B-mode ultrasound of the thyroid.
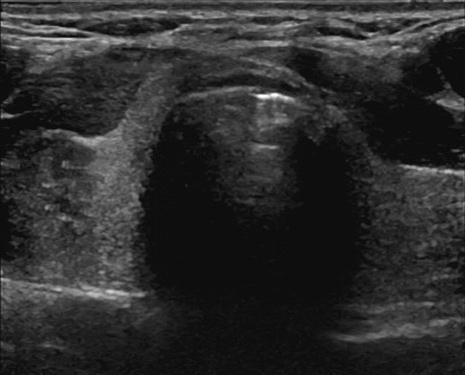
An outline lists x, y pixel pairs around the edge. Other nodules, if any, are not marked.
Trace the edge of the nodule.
[87, 138, 32, 138, 10, 149, 1, 161, 0, 254, 6, 264, 41, 263, 71, 250, 95, 229, 104, 201, 105, 160, 100, 149]
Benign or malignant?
Biopsy result: malignant.